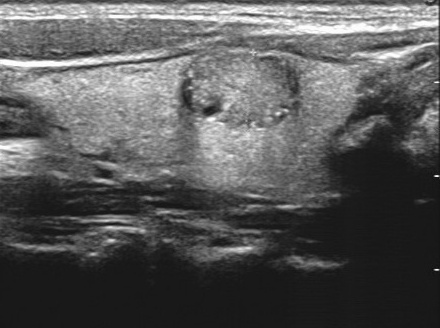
B-mode ultrasound of the thyroid.
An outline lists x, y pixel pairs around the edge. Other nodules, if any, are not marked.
{"nodules": [{"outline": [184, 70, 180, 89, 189, 107, 200, 115, 224, 121, 235, 127, 263, 128, 285, 119, 294, 105, 297, 86, 293, 73, 283, 60, 270, 53, 214, 49, 200, 54]}], "biopsy": "benign"}